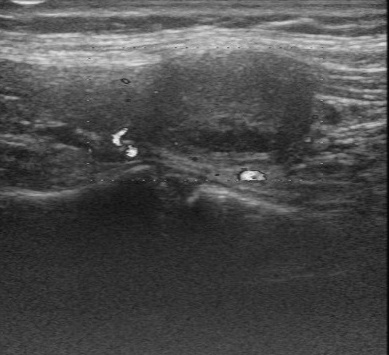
Thyroid ultrasound.
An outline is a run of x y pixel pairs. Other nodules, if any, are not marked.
The nodule is at 312 85 300 63 274 55 206 57 157 66 127 79 111 98 107 143 121 159 186 178 246 178 280 167 299 152 314 124. Needle biopsy: benign.